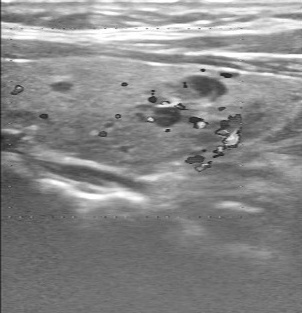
Thyroid ultrasound.
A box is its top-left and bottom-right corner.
A focal thyroid nodule is seen at (134, 73), (264, 149). It was benign on biopsy.